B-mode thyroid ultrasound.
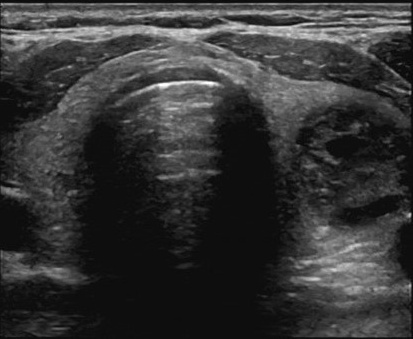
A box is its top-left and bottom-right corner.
Biopsy-proven benign nodule at (291, 94), (412, 233).